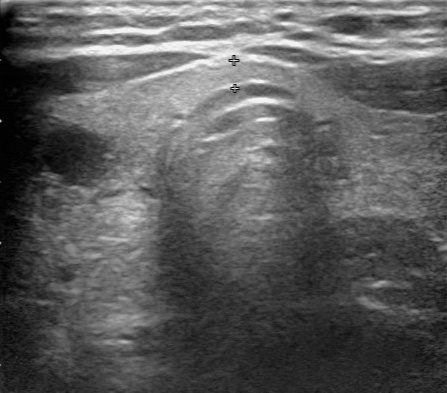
B-mode ultrasound of the thyroid.
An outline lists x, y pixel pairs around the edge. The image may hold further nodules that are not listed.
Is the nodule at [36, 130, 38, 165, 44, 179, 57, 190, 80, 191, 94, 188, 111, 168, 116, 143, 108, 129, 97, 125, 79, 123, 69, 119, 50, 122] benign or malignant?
Benign.